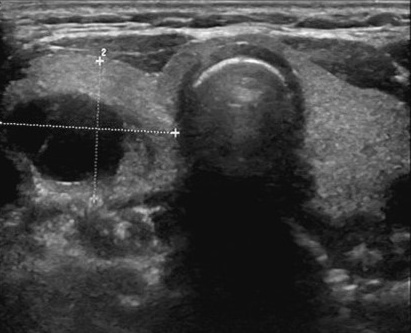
Still image from a thyroid ultrasound examination.
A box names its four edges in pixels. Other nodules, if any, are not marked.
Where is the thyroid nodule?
left=0, top=88, right=177, bottom=205
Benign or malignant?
Cytology from needle biopsy was benign.